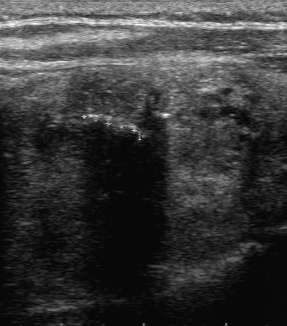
Still image from a thyroid ultrasound examination.
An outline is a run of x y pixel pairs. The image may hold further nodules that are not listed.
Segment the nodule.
190 90 183 83 181 70 160 63 78 68 67 76 46 111 43 125 54 131 68 133 104 131 137 144 145 143 164 127 170 117 186 106
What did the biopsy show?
Benign.